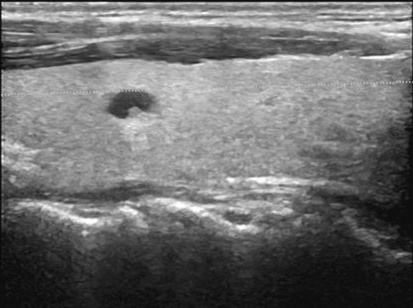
B-mode thyroid ultrasound.
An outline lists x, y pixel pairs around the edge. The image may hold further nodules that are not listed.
There is a thyroid nodule at [103, 111, 115, 119, 123, 121, 142, 113, 152, 113, 157, 116, 162, 112, 160, 103, 152, 93, 144, 89, 128, 88, 111, 93]. Cytology from needle biopsy was benign.